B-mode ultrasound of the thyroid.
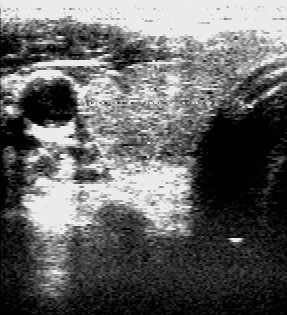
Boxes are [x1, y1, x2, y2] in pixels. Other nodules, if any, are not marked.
{"nodules": [{"box": [82, 60, 215, 162]}], "biopsy": "benign"}